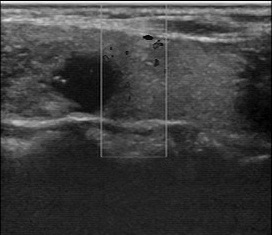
Still image from a thyroid ultrasound examination.
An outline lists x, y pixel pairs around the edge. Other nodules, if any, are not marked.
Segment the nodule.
[70, 50, 62, 54, 54, 63, 50, 79, 50, 87, 79, 111, 89, 116, 97, 116, 118, 99, 122, 88, 123, 74, 117, 61, 104, 51, 85, 48]
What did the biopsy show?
Benign.